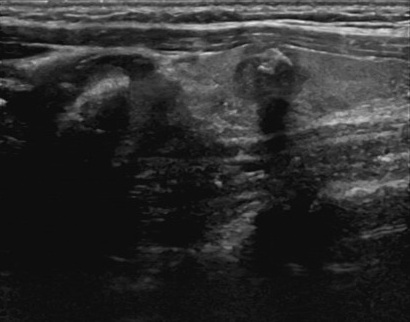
Grey-scale thyroid ultrasound image.
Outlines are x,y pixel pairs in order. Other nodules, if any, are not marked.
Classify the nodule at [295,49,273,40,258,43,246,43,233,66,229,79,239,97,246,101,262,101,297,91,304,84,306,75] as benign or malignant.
Malignant.